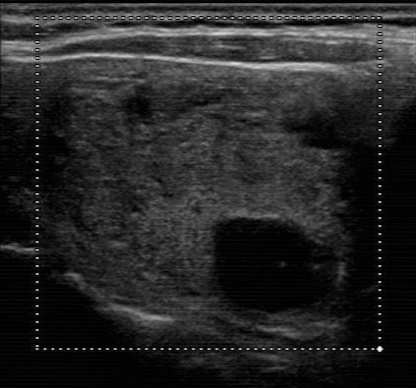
Ultrasound image of the thyroid gland.
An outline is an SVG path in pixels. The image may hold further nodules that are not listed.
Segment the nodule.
M214 226L208 238L210 282L222 303L237 315L266 325L291 326L322 319L337 303L342 266L338 251L323 237L291 221L248 215L224 218Z
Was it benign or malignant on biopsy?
Benign.